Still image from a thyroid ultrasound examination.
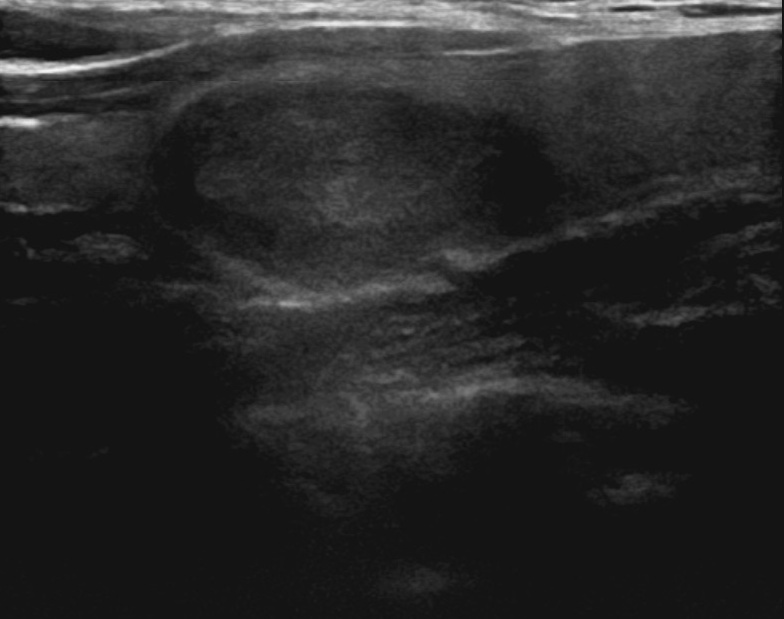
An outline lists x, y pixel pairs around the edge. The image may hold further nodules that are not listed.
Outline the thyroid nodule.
[137, 179, 146, 221, 172, 256, 271, 291, 400, 278, 587, 206, 587, 167, 572, 137, 435, 87, 379, 82, 207, 93, 158, 120]
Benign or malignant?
Benign.